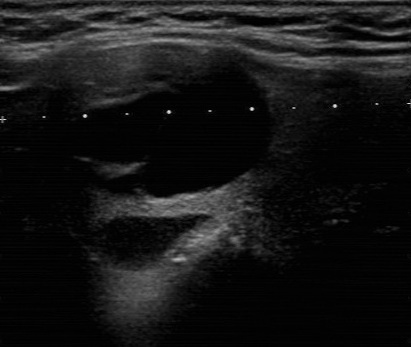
Neck ultrasound showing the thyroid, grey scale.
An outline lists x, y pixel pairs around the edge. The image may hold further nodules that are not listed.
Ultrasound: The nodule is at [250, 63, 211, 56, 127, 64, 71, 85, 65, 113, 77, 231, 103, 268, 142, 270, 169, 257, 218, 214, 273, 136, 274, 105, 267, 80].
Biopsy: benign.